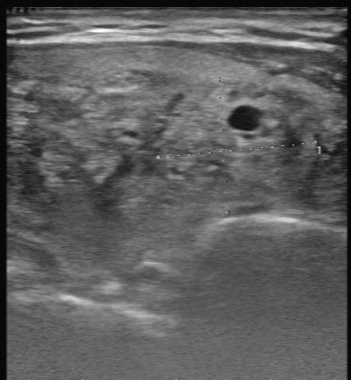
Neck ultrasound showing the thyroid, grey scale.
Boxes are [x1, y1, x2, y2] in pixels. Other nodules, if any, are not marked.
{"nodules": [{"box": [161, 81, 322, 213]}], "biopsy": "benign"}